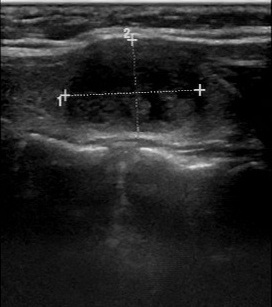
Neck ultrasound showing the thyroid, grey scale.
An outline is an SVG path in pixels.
Ultrasound: A nodule is marked at M212 83L201 65L170 46L136 39L112 43L71 56L62 101V122L72 128L169 136L204 121L210 107Z.
Biopsy: malignant.